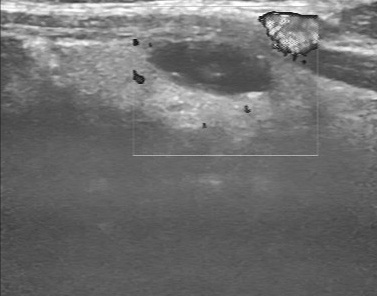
Still image from a thyroid ultrasound examination.
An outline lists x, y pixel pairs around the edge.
Biopsy-proven benign nodule at [133, 36, 137, 57, 146, 70, 196, 96, 261, 100, 274, 94, 279, 87, 278, 75, 263, 46, 243, 36, 184, 27, 156, 29].